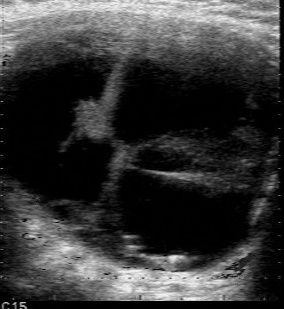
Neck ultrasound showing the thyroid, grey scale.
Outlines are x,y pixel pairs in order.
Finding: Thyroid nodule: [4,51,0,173,13,202,36,222,114,268,160,275,217,267,256,236,284,151,284,91,263,43,79,27,42,32].
Biopsy outcome: benign.